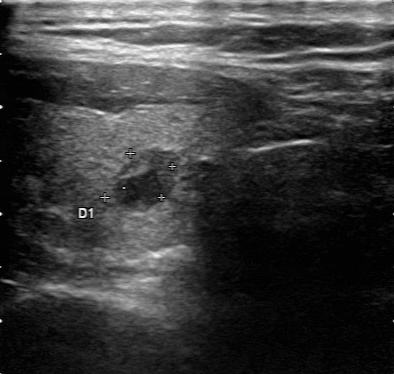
Grey-scale thyroid ultrasound image.
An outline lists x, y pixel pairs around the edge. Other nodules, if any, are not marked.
{"nodules": [{"outline": [187, 149, 172, 140, 149, 139, 132, 146, 107, 176, 102, 187, 100, 205, 103, 209, 120, 215, 139, 215, 158, 209, 176, 191, 190, 163, 191, 157]}], "biopsy": "benign"}